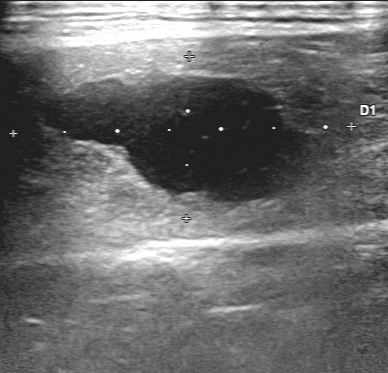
Neck ultrasound showing the thyroid, grey scale.
Calipers are visible.
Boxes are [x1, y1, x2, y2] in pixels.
There is a thyroid nodule at [38, 78, 296, 201]. It was benign on biopsy.